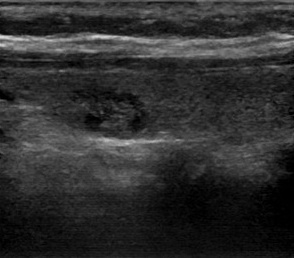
Thyroid sonogram, B-mode.
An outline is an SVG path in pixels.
Finding: A nodule is marked at M68 101V114L72 125L101 138H126L143 130L146 118L143 105L136 96L126 91L83 90L75 93Z.
Biopsy outcome: benign.